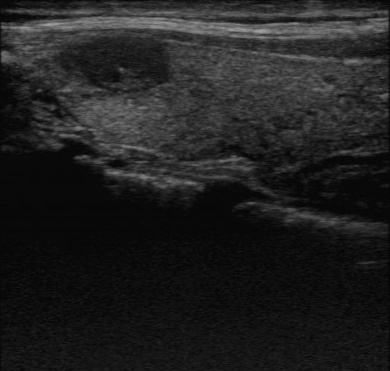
B-mode ultrasound of the thyroid.
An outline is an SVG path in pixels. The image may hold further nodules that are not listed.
A nodule is marked at M52 49L62 81L76 84L81 95L108 98L145 93L170 86L176 78L171 62V48L153 36L93 33L74 36Z. Biopsy result: malignant.